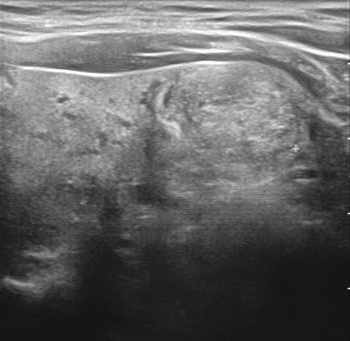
Neck ultrasound showing the thyroid, grey scale.
Calipers are visible.
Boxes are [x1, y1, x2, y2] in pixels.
A thyroid nodule, benign on biopsy, at [149, 67, 308, 169]. Its width is about half of the image's.